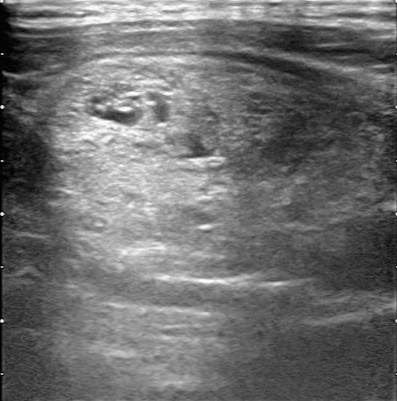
B-mode thyroid ultrasound.
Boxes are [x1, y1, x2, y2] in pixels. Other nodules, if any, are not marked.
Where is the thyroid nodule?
[31, 50, 397, 251]
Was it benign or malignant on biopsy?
It was benign on biopsy.